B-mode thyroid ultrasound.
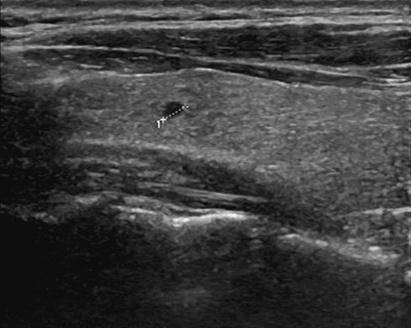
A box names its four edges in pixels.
A nodule is marked at left=157, top=99, right=187, bottom=120. It is recorded as benign.